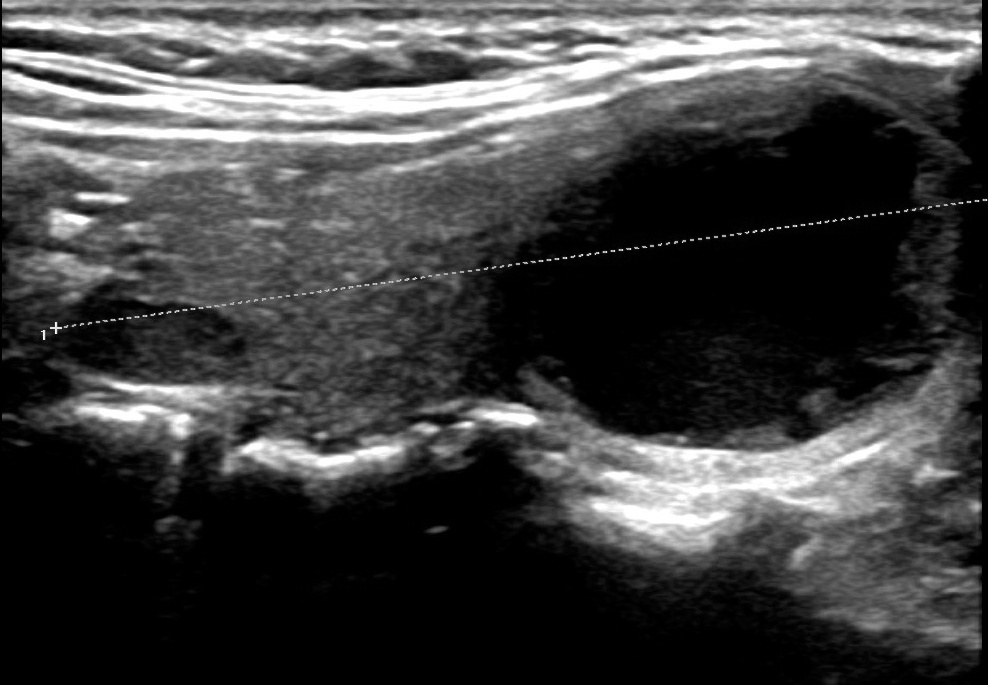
Thyroid sonogram, B-mode.
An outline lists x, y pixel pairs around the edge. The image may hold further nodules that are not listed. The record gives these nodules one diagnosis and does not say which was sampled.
{"nodules": [{"outline": [70, 306, 65, 331, 70, 365, 93, 375, 138, 387, 220, 390, 245, 375, 253, 338, 231, 320, 193, 301, 141, 292, 107, 279, 87, 289]}, {"outline": [966, 159, 916, 112, 814, 65, 650, 111, 486, 229, 409, 240, 453, 274, 434, 317, 463, 329, 458, 399, 533, 406, 548, 429, 651, 453, 775, 458, 876, 416, 938, 369, 954, 338]}], "recorded_diagnosis": "benign"}